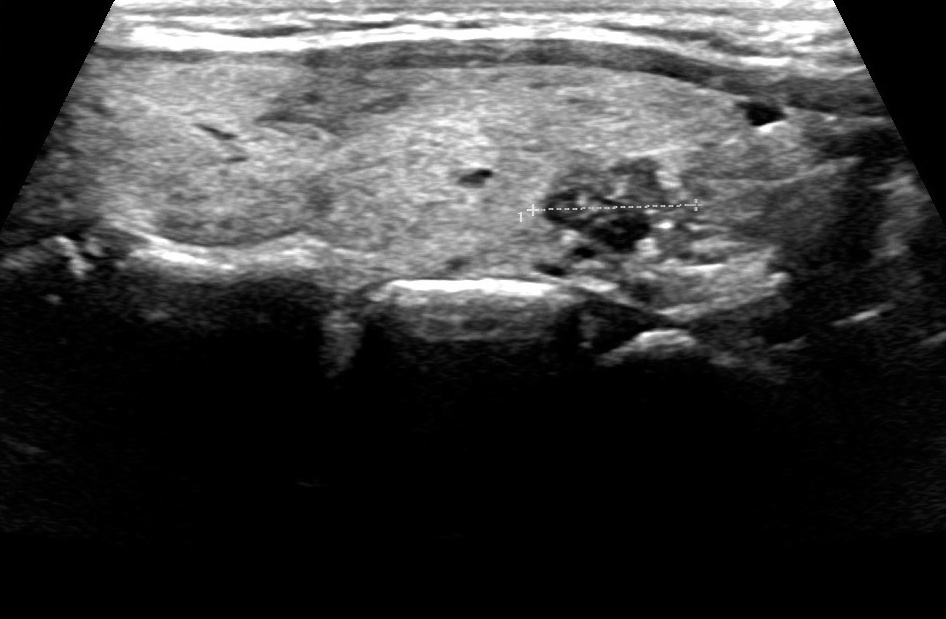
B-mode thyroid ultrasound.
The image carries calipers.
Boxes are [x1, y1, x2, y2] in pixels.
nodule: [516, 153, 701, 311]
biopsy: malignant